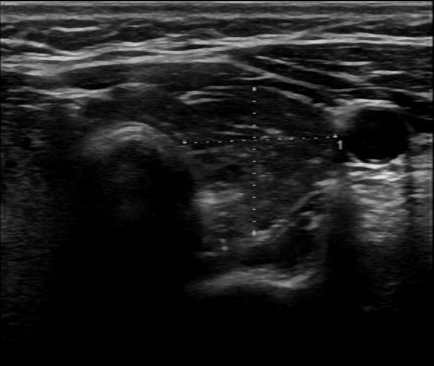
B-mode thyroid ultrasound.
Calipers have been placed.
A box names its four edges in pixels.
Findings: A focal thyroid nodule is seen at left=186, top=87, right=338, bottom=237.
Cytology: benign.